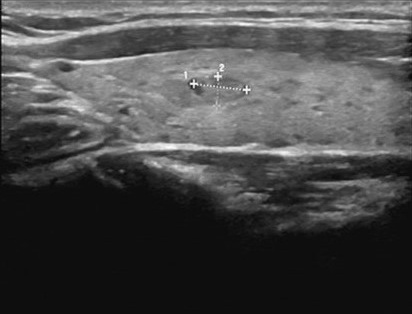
Neck ultrasound showing the thyroid, grey scale.
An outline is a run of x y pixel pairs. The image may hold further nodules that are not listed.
Biopsy-proven benign nodule at 186 86 187 89 193 93 204 103 212 106 217 106 230 101 239 100 243 98 249 92 250 88 245 81 237 77 218 73 205 74 188 79.